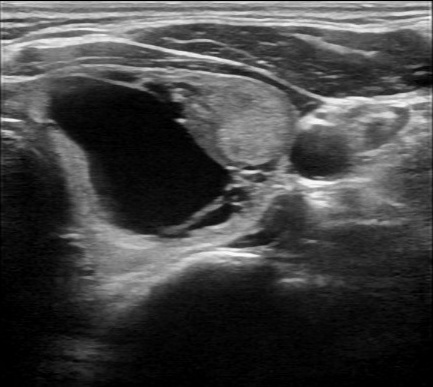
Neck ultrasound showing the thyroid, grey scale.
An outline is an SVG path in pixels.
Biopsy-proven benign nodule at M48 76L44 108L83 158L94 198L117 228L183 241L263 211L276 192L298 112L282 90L234 73L75 62Z.